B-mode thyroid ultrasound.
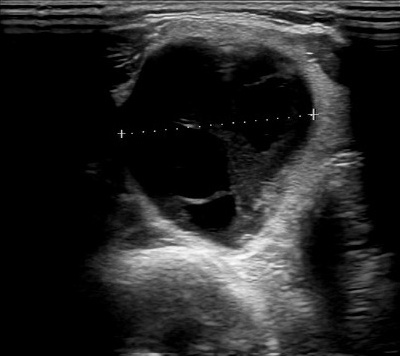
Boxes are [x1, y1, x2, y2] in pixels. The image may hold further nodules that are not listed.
{"nodules": [{"box": [115, 38, 317, 249]}], "biopsy": "benign"}